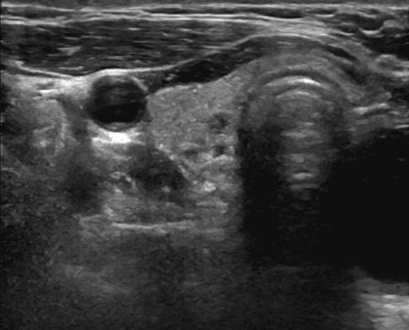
B-mode thyroid ultrasound.
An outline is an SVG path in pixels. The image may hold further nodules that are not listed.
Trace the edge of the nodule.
M215 114H205L186 146L188 157L195 162L215 161L222 155L225 121Z
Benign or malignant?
Cytology from needle biopsy was benign.